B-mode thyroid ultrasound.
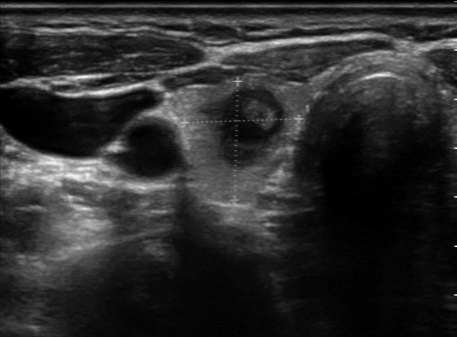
The image carries calipers.
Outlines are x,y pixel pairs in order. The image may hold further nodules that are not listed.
There is a thyroid nodule at [263,85,246,87,200,105,200,114,213,123,218,134,219,156,230,168,236,171,253,168,265,158,284,129,286,116,284,108,275,92]. Biopsy result: benign.